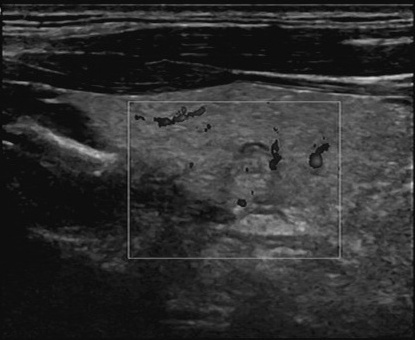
Ultrasound image of the thyroid gland.
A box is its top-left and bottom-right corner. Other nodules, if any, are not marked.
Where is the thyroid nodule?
(163, 144), (284, 214)
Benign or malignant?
It was benign on biopsy.